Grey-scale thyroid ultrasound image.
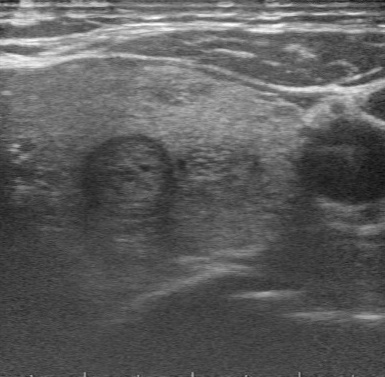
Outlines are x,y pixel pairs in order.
Malignant nodule (needle biopsy): [151,133,114,138,92,158,89,198,108,218,148,217,164,207,170,190,171,169,165,148]. Its width is about a fifth of the image's.